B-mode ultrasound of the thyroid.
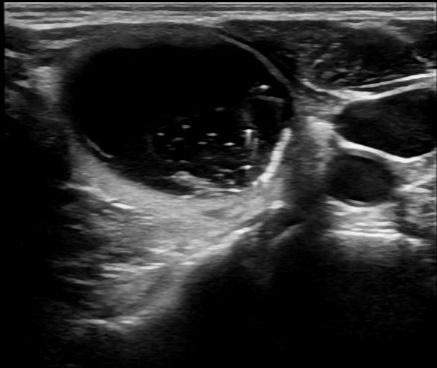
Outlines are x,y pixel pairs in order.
Findings: A nodule is marked at [70,64,62,79,60,106,75,139,120,176,158,191,195,197,238,193,271,164,289,127,293,99,287,87,256,54,231,39,143,38,95,50]. Its width is about half of the image's.
Cytology: benign.